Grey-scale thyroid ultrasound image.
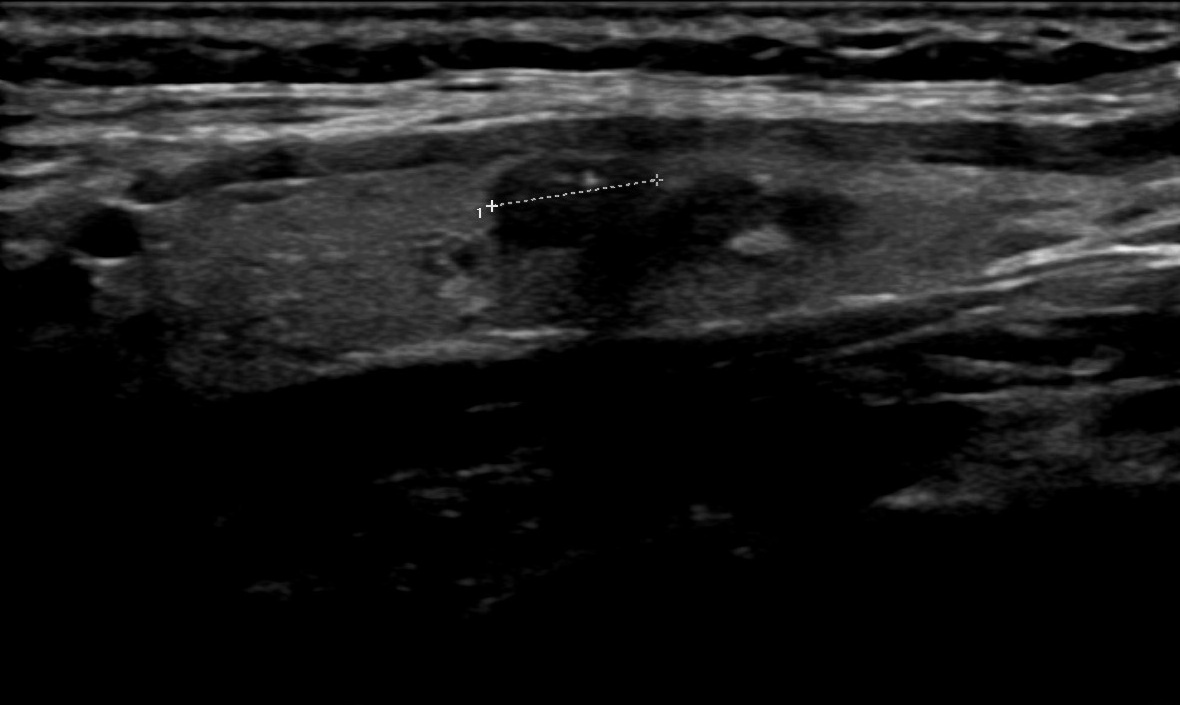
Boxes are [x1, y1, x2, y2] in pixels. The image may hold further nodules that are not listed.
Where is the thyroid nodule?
[411, 152, 867, 328]
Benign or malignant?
Needle biopsy: benign.